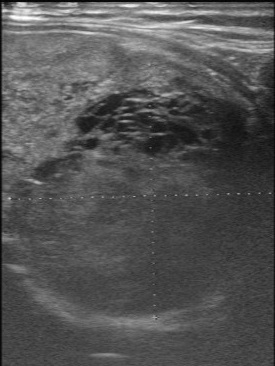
Still image from a thyroid ultrasound examination.
The image carries calipers.
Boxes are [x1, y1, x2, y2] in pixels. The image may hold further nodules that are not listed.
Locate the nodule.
[0, 60, 275, 325]
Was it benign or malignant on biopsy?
Benign on needle biopsy.